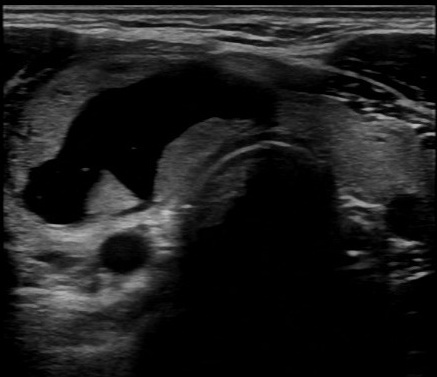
B-mode ultrasound of the thyroid.
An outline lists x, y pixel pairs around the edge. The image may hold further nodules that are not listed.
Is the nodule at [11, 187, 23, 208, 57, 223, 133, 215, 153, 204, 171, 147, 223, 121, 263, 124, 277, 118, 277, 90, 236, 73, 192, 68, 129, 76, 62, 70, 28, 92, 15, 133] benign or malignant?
Needle biopsy: benign.